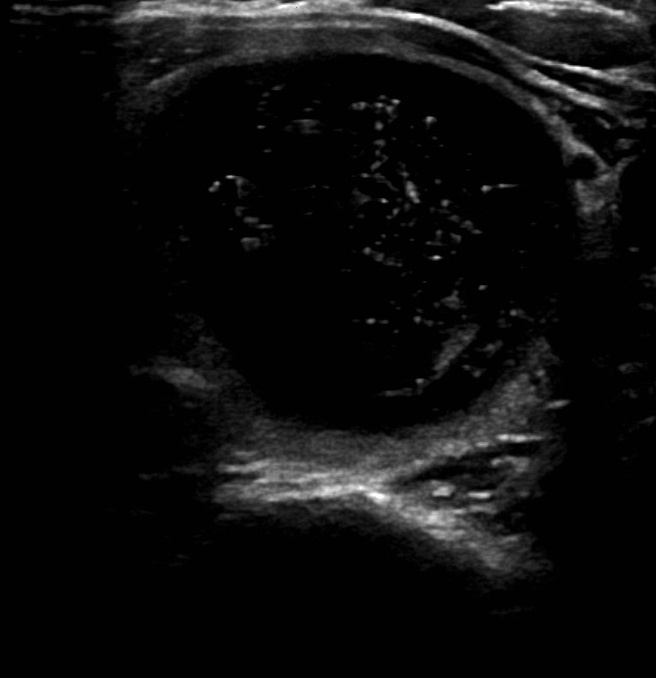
Thyroid sonogram, B-mode.
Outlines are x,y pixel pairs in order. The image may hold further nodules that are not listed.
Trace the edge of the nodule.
[137,87,106,160,105,285,122,345,168,403,255,444,366,463,465,439,566,343,580,208,561,139,502,85,411,57,291,46,192,52]
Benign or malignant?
It was benign on biopsy.